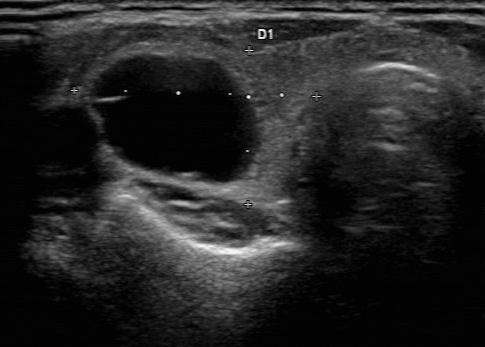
Still image from a thyroid ultrasound examination.
The image carries calipers.
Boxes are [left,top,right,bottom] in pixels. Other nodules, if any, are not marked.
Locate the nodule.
[88,51,262,187]
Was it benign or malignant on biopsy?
Benign.